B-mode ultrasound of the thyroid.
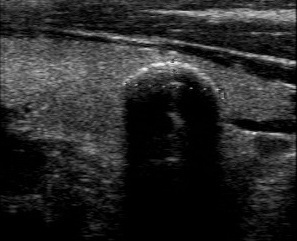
The image carries calipers.
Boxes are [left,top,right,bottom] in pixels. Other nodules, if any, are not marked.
Ultrasound: A focal thyroid nodule is seen at [118,61,221,125].
Biopsy: benign.